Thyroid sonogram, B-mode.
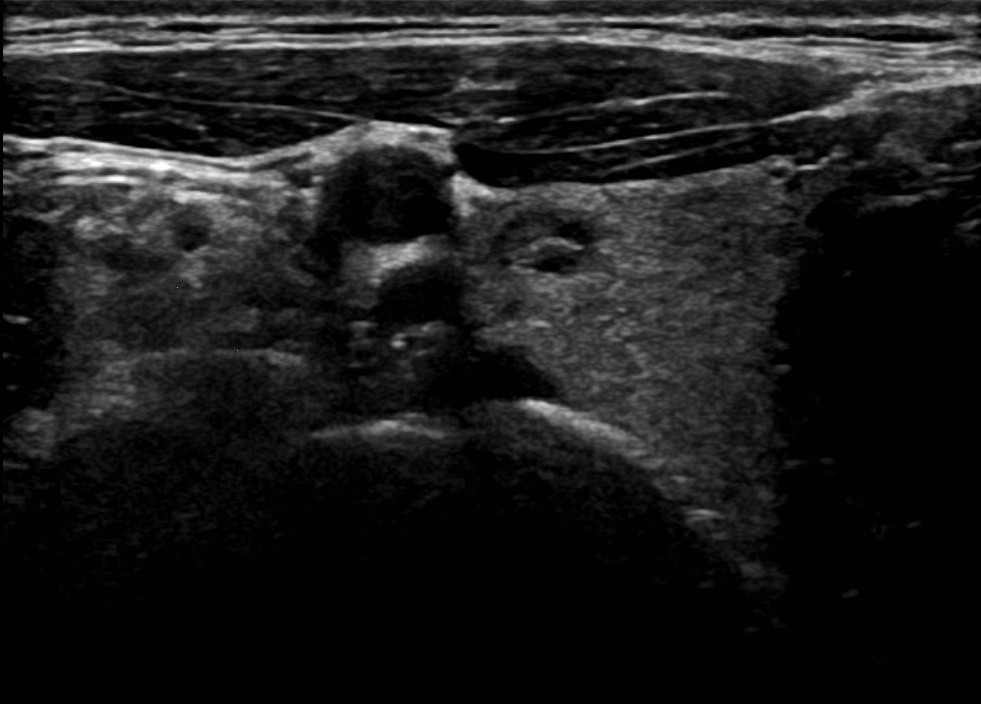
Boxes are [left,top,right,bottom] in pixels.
Ultrasound: A focal thyroid nodule is seen at [492,209,600,278]. It spans about a tenth of the image width.
Diagnosis: benign.